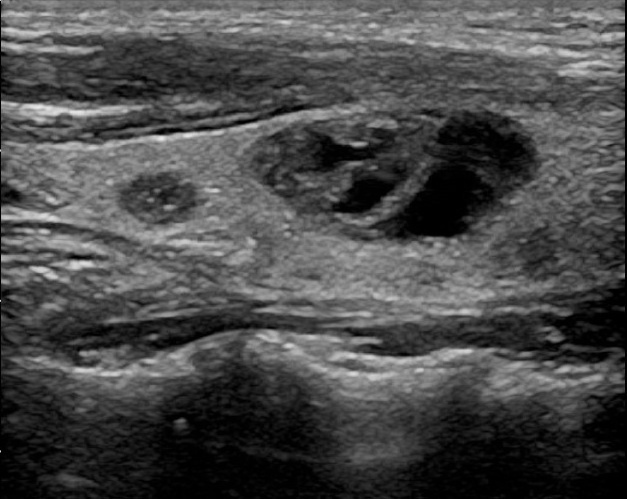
Still image from a thyroid ultrasound examination.
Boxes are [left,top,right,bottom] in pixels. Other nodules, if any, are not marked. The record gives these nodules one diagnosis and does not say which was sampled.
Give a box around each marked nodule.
There are two marked nodules (left to right): [119,173,194,224]; [244,111,534,239].
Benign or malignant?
One diagnosis is recorded for this image: benign.